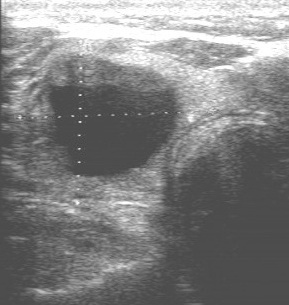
Still image from a thyroid ultrasound examination.
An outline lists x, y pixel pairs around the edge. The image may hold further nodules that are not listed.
{"nodules": [{"outline": [71, 51, 49, 71, 45, 81, 48, 136, 59, 165, 90, 176, 122, 176, 150, 161, 168, 139, 177, 110, 166, 77, 152, 67, 112, 60, 82, 50]}], "biopsy": "benign"}